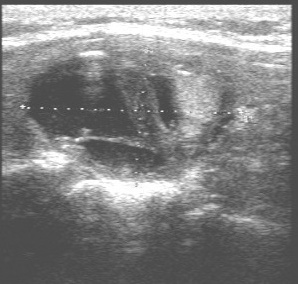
Thyroid sonogram, B-mode.
Calipers are visible.
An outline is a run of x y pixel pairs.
Findings: The nodule is at 26 89 27 113 50 142 94 168 131 177 163 175 192 162 212 142 227 111 222 80 209 68 174 53 120 46 89 46 63 54 39 70.
Cytology: benign.